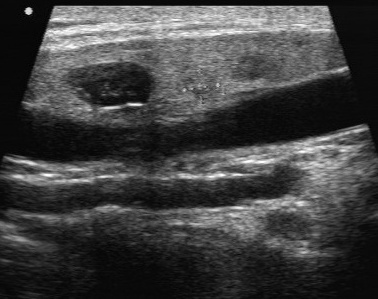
B-mode ultrasound of the thyroid.
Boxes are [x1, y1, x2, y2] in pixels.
Biopsy-proven benign nodule at [60, 58, 154, 107].